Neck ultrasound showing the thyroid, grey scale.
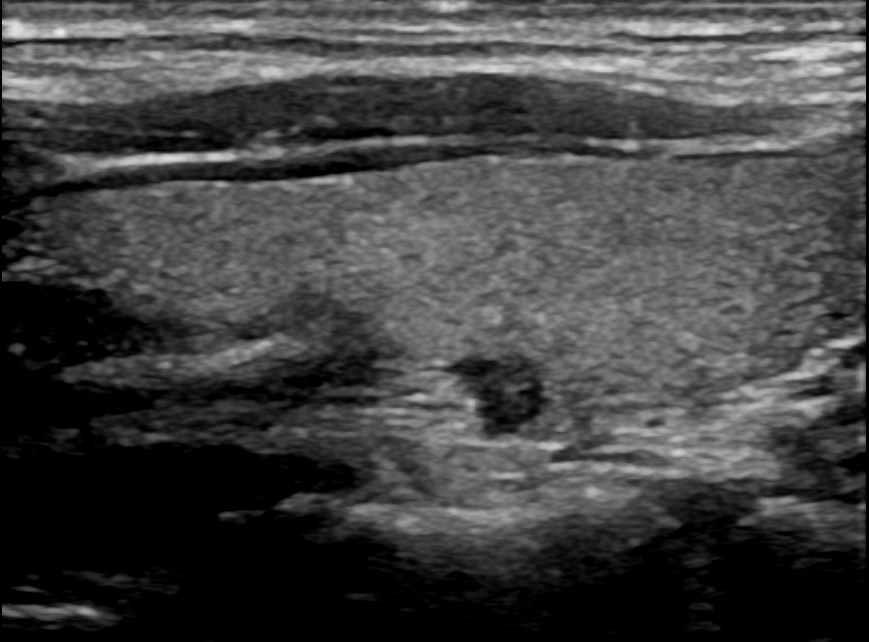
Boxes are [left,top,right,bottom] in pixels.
A thyroid nodule, malignant on biopsy, at [443,347,552,438].